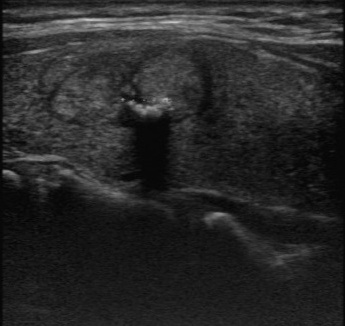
Neck ultrasound showing the thyroid, grey scale.
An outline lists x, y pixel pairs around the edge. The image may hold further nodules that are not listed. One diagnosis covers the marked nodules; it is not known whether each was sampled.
{"nodules": [{"outline": [58, 65, 43, 102, 46, 114, 65, 126, 100, 123, 115, 119, 121, 106, 118, 74, 111, 65, 96, 59, 73, 57]}, {"outline": [201, 58, 176, 46, 164, 45, 154, 46, 123, 63, 123, 96, 128, 112, 135, 117, 164, 120, 184, 113, 204, 96, 199, 75]}], "recorded_diagnosis": "benign"}